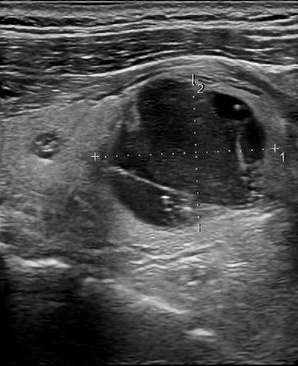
Grey-scale thyroid ultrasound image.
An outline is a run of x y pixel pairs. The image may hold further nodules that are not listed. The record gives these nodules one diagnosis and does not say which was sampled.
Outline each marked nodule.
Two nodules are marked, from left to right: 54 131 44 130 37 132 32 136 30 140 31 150 37 157 43 161 54 157 60 152 62 148 61 139 58 133; 109 106 93 134 92 164 120 210 146 227 192 233 232 221 256 204 277 172 279 136 268 117 247 99 204 80 151 75 136 82.
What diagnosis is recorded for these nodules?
The diagnosis recorded for this image is benign.